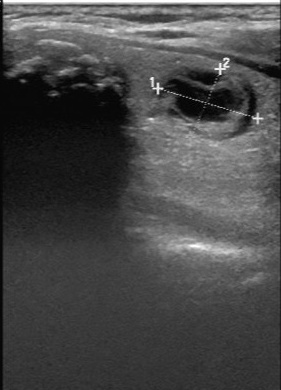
Grey-scale thyroid ultrasound image.
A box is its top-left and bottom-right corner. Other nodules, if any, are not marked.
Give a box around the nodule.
(145, 64), (262, 141)
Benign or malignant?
Malignant.